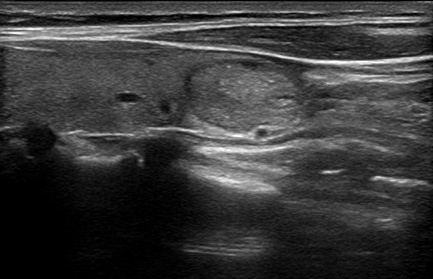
Grey-scale thyroid ultrasound image.
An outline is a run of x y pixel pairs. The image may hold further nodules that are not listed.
There is a thyroid nodule at 184 75 181 92 188 116 249 140 264 142 290 135 304 122 312 104 307 86 297 71 262 60 198 59 189 65. It was benign on biopsy.